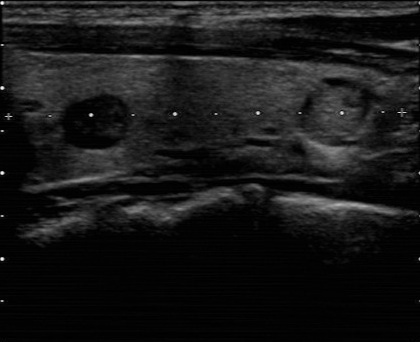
Still image from a thyroid ultrasound examination.
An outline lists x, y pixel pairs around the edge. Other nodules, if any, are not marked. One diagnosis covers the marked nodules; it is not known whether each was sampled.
Two nodules are marked, from left to right: [128, 105, 118, 96, 104, 92, 91, 94, 80, 99, 72, 98, 63, 107, 61, 125, 64, 133, 64, 142, 81, 149, 104, 151, 120, 145, 129, 136, 134, 122]; [322, 76, 312, 85, 306, 94, 304, 104, 298, 116, 299, 130, 307, 139, 319, 144, 342, 149, 358, 147, 371, 98, 366, 83, 352, 77]. The diagnosis recorded for this image is benign.